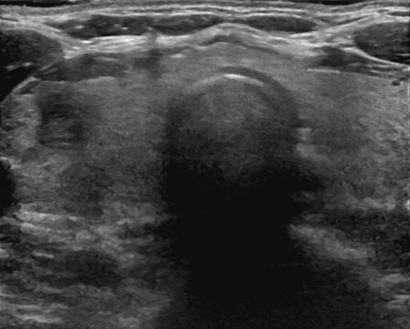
Thyroid sonogram, B-mode.
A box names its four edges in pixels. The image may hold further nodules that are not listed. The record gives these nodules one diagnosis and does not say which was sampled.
Two nodules are marked, from left to right: left=32, top=89, right=94, bottom=150; left=52, top=159, right=110, bottom=222. The diagnosis recorded for this image is malignant.